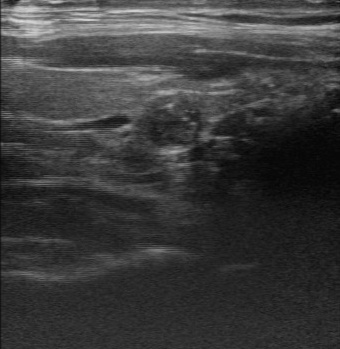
Neck ultrasound showing the thyroid, grey scale.
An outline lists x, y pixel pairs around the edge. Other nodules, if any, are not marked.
{"nodules": [{"outline": [206, 97, 201, 94, 179, 90, 167, 94, 149, 95, 142, 101, 134, 119, 136, 144, 142, 151, 154, 155, 165, 149, 184, 150, 195, 147, 210, 125, 208, 112, 209, 101]}], "biopsy": "malignant"}